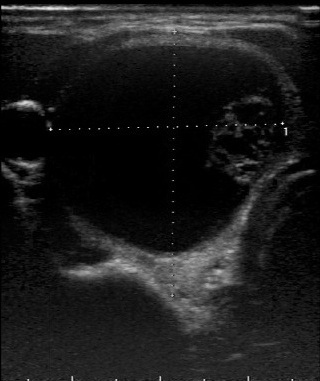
Still image from a thyroid ultrasound examination.
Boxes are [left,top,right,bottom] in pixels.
A nodule is marked at [49,41,288,258]. It spans about three quarters of the image width. Benign on needle biopsy.